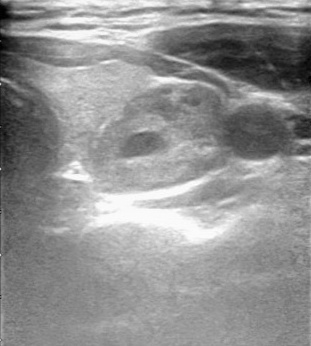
Neck ultrasound showing the thyroid, grey scale.
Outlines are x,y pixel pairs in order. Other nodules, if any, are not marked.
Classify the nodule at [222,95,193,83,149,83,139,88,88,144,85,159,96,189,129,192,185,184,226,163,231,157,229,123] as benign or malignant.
It was benign on biopsy.